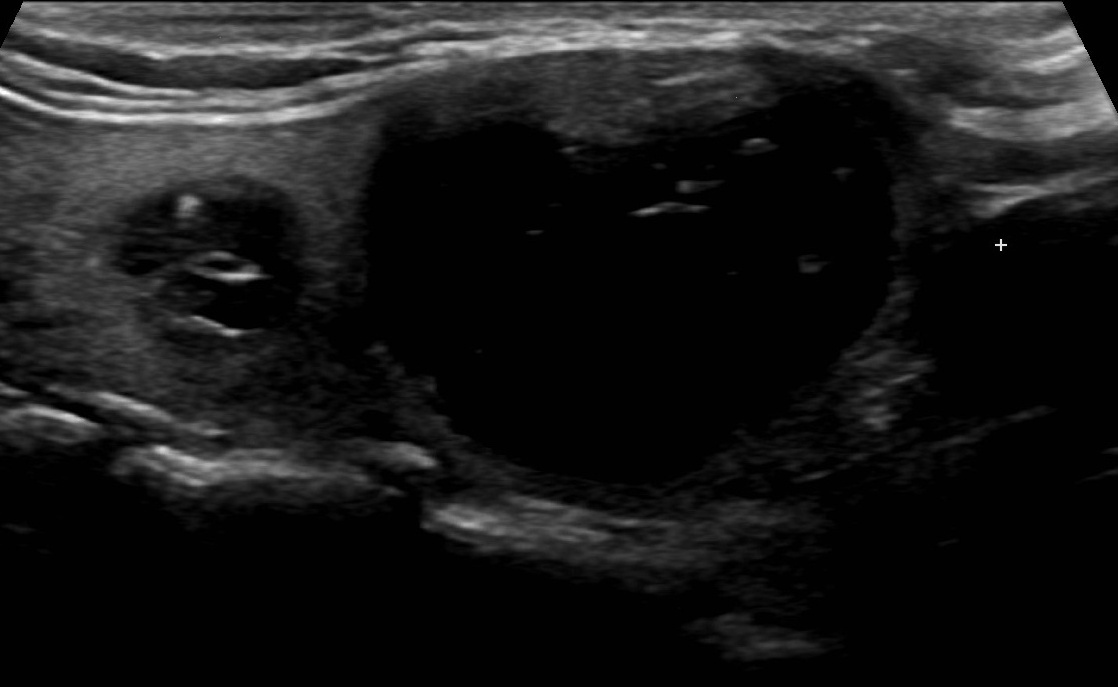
Neck ultrasound showing the thyroid, grey scale.
Calipers are visible.
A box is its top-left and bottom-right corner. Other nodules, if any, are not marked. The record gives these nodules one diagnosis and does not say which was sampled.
Findings: There are two marked nodules (left to right): (95, 162), (305, 346); (349, 62), (936, 493).
Recorded diagnosis: benign, recorded for the image as a whole.